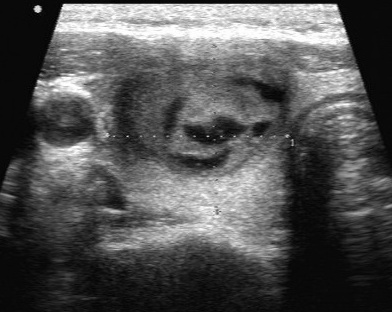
Neck ultrasound showing the thyroid, grey scale.
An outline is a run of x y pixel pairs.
A nodule is marked at 101 127 101 140 123 169 197 185 222 182 248 172 281 143 296 116 299 82 284 60 264 51 155 46 137 53 115 75. Biopsy result: benign.